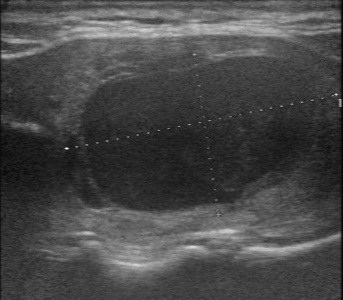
Neck ultrasound showing the thyroid, grey scale.
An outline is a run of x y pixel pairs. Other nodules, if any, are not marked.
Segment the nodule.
336 83 326 68 306 58 223 47 89 67 75 87 63 150 71 191 93 206 166 216 221 216 281 198 306 174 333 118
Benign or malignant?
Biopsy result: benign.